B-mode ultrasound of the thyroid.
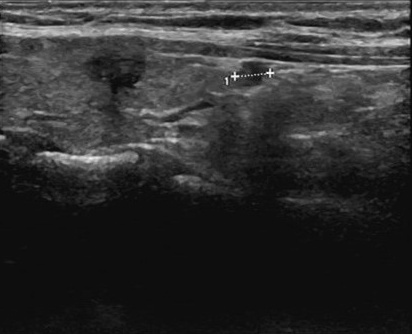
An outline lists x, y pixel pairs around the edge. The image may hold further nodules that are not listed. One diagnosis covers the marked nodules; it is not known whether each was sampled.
There are two marked nodules (left to right): [85, 58, 83, 72, 85, 75, 94, 80, 121, 88, 133, 88, 145, 74, 145, 62, 142, 56, 127, 54, 118, 49, 97, 52]; [271, 68, 256, 63, 236, 65, 230, 73, 228, 83, 236, 88, 258, 88, 268, 80]. One diagnosis is recorded for this image: malignant.